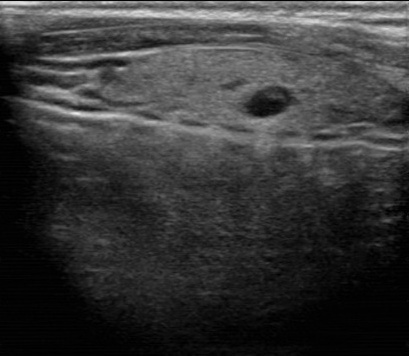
Thyroid sonogram, B-mode.
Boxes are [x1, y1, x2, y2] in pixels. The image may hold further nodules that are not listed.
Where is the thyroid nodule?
[246, 85, 293, 118]
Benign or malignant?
It is recorded as benign.